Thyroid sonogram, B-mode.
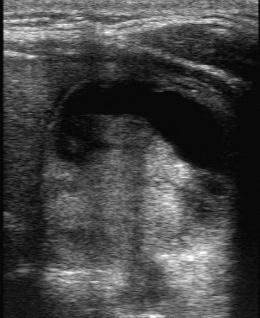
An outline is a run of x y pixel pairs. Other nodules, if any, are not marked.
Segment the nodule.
45 108 38 130 37 233 48 257 58 262 117 262 187 248 222 223 238 183 237 137 203 101 155 81 79 79 62 87
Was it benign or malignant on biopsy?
Benign.